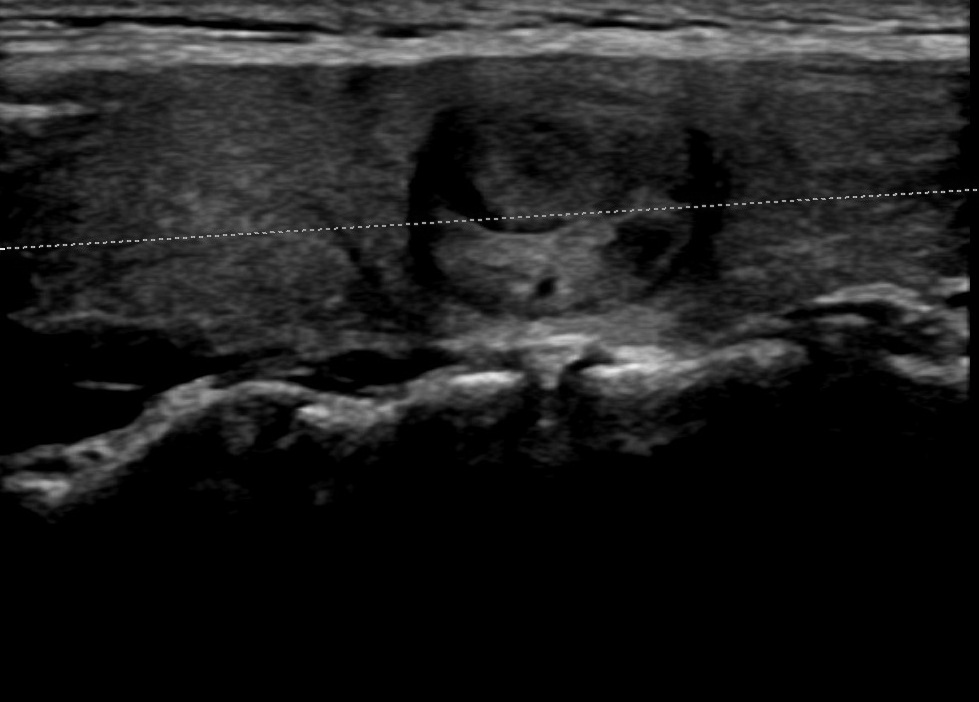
Grey-scale thyroid ultrasound image.
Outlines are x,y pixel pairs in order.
A focal thyroid nodule is seen at [408,151,400,229,421,277,514,318,661,301,706,273,723,246,723,151,672,96,604,88,458,96,426,118]. It was benign on biopsy.